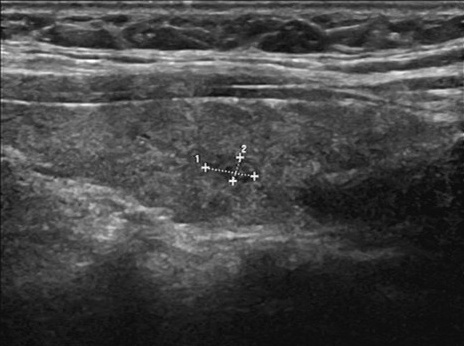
Still image from a thyroid ultrasound examination.
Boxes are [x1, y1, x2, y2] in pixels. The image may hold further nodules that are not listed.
A small thyroid nodule at [203, 153, 258, 187], recorded as malignant.